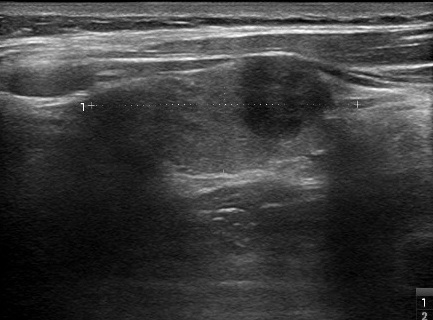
Neck ultrasound showing the thyroid, grey scale.
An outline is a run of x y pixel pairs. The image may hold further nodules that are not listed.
Ultrasound: The nodule is at 230 76 230 91 246 127 266 139 283 144 296 141 313 123 330 115 337 108 328 83 305 64 278 59 247 60 237 64.
Biopsy: malignant.